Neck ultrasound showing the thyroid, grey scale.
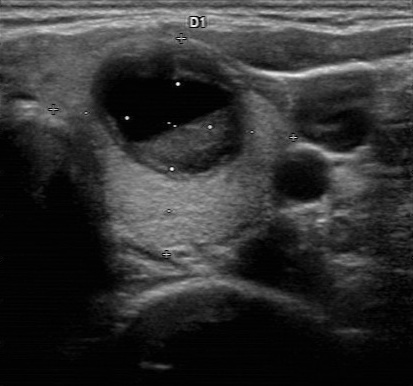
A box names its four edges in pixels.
The nodule is at left=89, top=42, right=242, bottom=173. Its width is about two fifths of the image's. Benign on needle biopsy.